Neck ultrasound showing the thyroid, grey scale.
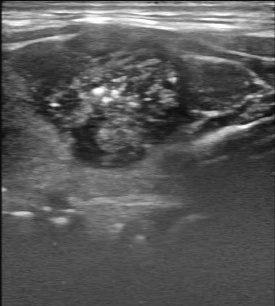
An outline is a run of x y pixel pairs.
A thyroid nodule, malignant on biopsy, at 3 60 19 80 18 98 23 109 55 133 77 166 108 170 135 167 148 160 150 147 203 119 195 108 195 62 150 32 84 30 36 39 9 50. Its width is about three quarters of the image's.